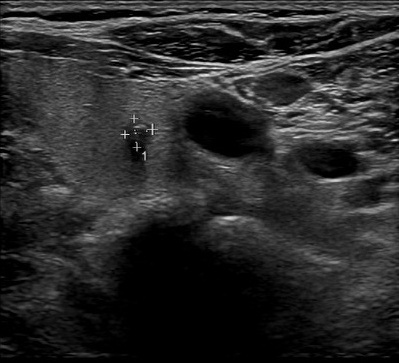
Thyroid sonogram, B-mode.
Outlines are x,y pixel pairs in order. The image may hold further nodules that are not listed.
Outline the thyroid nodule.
[134,117,129,120,121,133,121,146,122,150,128,157,140,160,145,158,150,152,153,146,155,131,152,123,147,119]
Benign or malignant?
Benign.